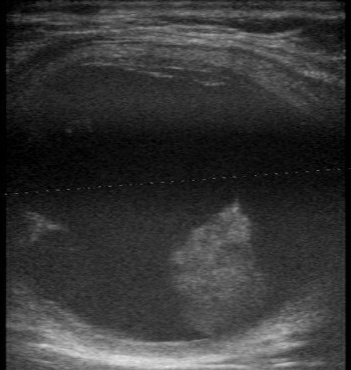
Thyroid sonogram, B-mode.
Calipers are visible.
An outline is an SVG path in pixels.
Biopsy-proven benign nodule at M5 90L6 316L150 351L257 334L346 305L345 136L265 80L232 66L128 56L69 64Z.